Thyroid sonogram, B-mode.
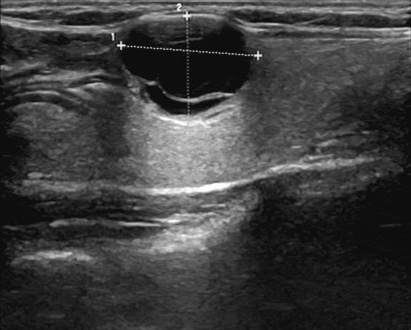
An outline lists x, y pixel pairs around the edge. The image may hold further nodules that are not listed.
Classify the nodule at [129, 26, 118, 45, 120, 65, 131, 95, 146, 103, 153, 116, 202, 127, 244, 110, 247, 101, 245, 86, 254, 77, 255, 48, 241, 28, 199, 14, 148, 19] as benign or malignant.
Needle biopsy: malignant.